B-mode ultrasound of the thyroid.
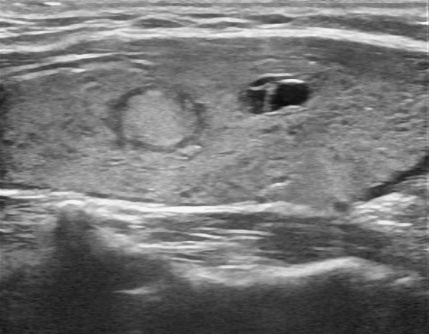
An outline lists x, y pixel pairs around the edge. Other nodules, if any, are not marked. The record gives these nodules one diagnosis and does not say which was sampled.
{"nodules": [{"outline": [118, 104, 116, 122, 121, 137, 150, 149, 170, 149, 192, 140, 202, 127, 202, 112, 198, 101, 168, 86, 136, 89, 126, 94]}, {"outline": [233, 106, 258, 118, 281, 118, 294, 116, 308, 110, 316, 100, 312, 84, 307, 79, 292, 73, 265, 72, 239, 82, 234, 92]}], "recorded_diagnosis": "benign"}